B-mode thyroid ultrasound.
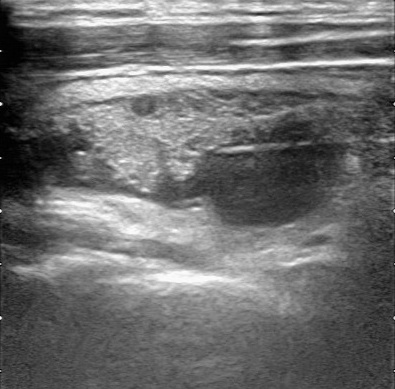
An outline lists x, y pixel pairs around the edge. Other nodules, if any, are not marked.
A thyroid nodule, benign on biopsy, at [9, 133, 15, 160, 34, 182, 234, 231, 315, 216, 395, 173, 395, 96, 373, 87, 115, 92, 23, 116].